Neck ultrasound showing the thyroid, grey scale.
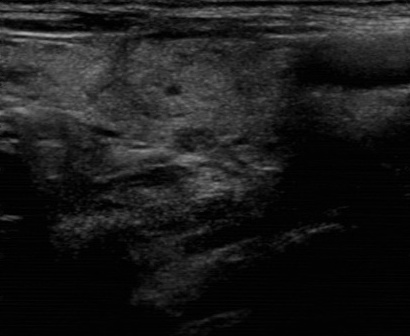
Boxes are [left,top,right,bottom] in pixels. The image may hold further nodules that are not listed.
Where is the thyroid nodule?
[115,36,236,114]
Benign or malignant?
Benign.